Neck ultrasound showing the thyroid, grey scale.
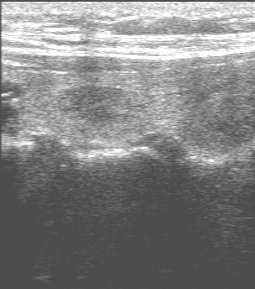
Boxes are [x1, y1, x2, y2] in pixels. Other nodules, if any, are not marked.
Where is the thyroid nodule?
[60, 80, 141, 136]
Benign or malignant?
Benign.